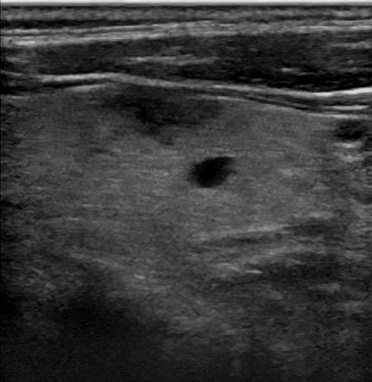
Neck ultrasound showing the thyroid, grey scale.
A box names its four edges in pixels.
A nodule is marked at left=185, top=153, right=238, bottom=191. It spans about an eighth of the image width. Benign on needle biopsy.